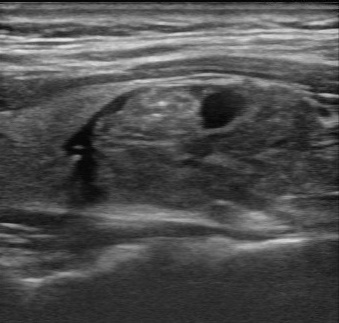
Grey-scale thyroid ultrasound image.
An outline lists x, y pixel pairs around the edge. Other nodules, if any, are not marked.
Thyroid nodule: [332, 137, 309, 95, 264, 77, 141, 83, 95, 99, 63, 134, 61, 178, 71, 197, 106, 205, 237, 208, 301, 189, 320, 172]. Benign on needle biopsy.